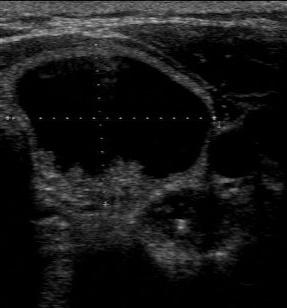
B-mode thyroid ultrasound.
Calipers are visible.
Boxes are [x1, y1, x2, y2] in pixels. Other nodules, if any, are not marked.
A nodule is marked at [6, 51, 215, 207]. Biopsy result: benign.